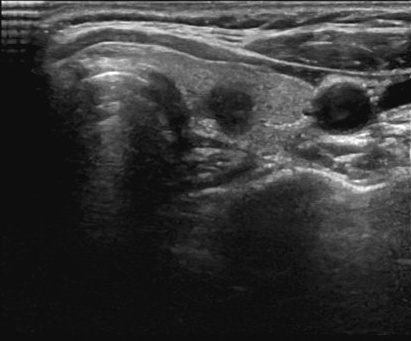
B-mode ultrasound of the thyroid.
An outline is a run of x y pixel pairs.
nodule: 204 89 202 99 221 134 234 140 246 140 254 128 257 99 253 81 231 80 215 84
biopsy: malignant